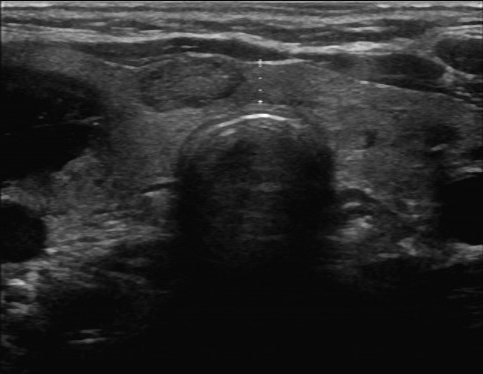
Still image from a thyroid ultrasound examination.
Calipers are visible.
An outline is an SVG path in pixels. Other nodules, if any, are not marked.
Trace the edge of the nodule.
M243 67L221 56L197 57L163 64L149 71L141 81L140 97L146 106L165 110L185 109L212 103L233 90L245 77Z
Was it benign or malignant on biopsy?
Benign.